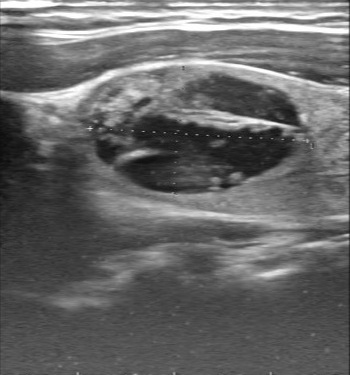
Thyroid sonogram, B-mode.
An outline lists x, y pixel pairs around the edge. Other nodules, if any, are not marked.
{"nodules": [{"outline": [77, 106, 81, 141, 88, 152, 129, 181, 160, 194, 208, 193, 291, 173, 312, 150, 312, 117, 299, 99, 227, 70, 191, 63, 159, 63, 115, 75, 87, 92]}], "biopsy": "benign"}